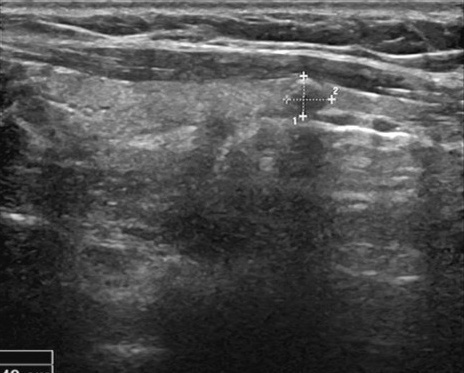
Thyroid sonogram, B-mode.
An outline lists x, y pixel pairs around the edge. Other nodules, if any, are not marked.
A small thyroid nodule at [286, 87, 285, 99, 288, 108, 296, 117, 315, 117, 328, 110, 334, 103, 336, 98, 333, 90, 327, 84, 311, 77, 299, 77, 294, 79], recorded as malignant.